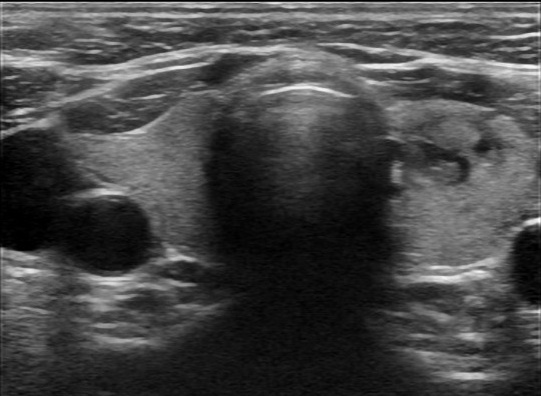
Grey-scale thyroid ultrasound image.
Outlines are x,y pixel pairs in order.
A focal thyroid nodule is seen at [404,119,401,151,410,172,442,187,461,187,493,176,504,168,506,152,516,144,499,134,478,115,465,111,426,107]. It was benign on biopsy.